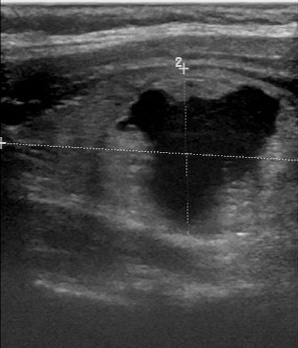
B-mode thyroid ultrasound.
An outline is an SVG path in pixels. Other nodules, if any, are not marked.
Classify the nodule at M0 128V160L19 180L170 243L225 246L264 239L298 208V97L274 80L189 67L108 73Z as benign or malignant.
Benign on needle biopsy.